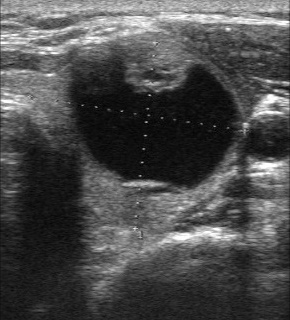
Neck ultrasound showing the thyroid, grey scale.
Calipers are visible.
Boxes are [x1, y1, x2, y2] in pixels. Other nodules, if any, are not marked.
A thyroid nodule, benign on biopsy, at [68, 33, 241, 193]. Its width is about three fifths of the image's.